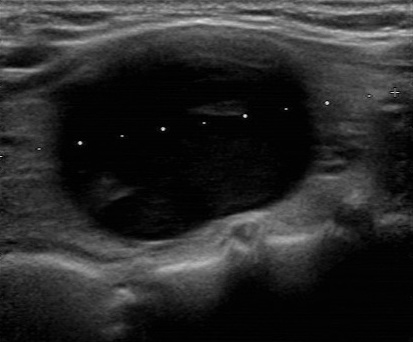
Thyroid sonogram, B-mode.
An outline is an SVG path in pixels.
nodule: M291 46L231 26H169L113 39L87 53L52 83L45 105L43 154L60 205L95 234L157 246L191 241L285 202L318 167L326 127L309 70Z
biopsy: benign